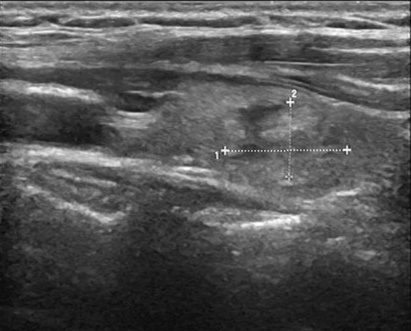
B-mode ultrasound of the thyroid.
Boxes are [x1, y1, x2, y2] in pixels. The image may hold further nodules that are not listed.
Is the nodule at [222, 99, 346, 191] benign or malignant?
Needle biopsy: benign.